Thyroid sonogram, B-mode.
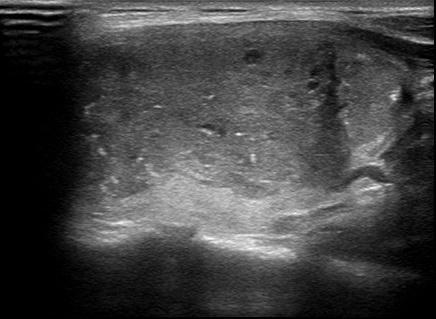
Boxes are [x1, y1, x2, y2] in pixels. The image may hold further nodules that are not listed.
{"nodules": [{"box": [83, 30, 411, 196]}], "biopsy": "malignant"}